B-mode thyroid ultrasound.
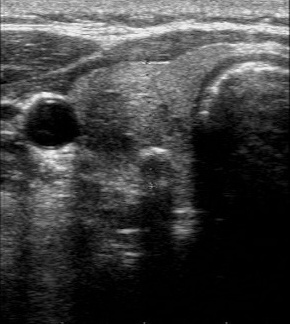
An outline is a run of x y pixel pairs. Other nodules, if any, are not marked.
Biopsy-proven malignant nodule at 104 75 91 95 78 144 93 155 145 172 169 169 192 137 189 118 194 106 171 72 151 62.